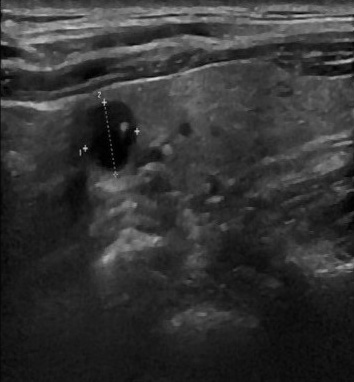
B-mode thyroid ultrasound.
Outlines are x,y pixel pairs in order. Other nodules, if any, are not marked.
There is a thyroid nodule at [121,101,101,102,92,106,87,113,90,131,87,146,87,160,92,167,107,175,118,173,127,167,139,132,137,117,131,106]. Its width is about a sixth of the image's. Biopsy result: benign.